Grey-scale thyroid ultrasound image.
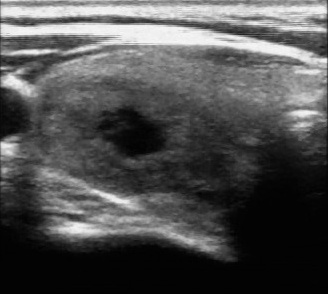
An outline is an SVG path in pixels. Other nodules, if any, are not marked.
Benign nodule (needle biopsy): M98 109L93 121L94 131L101 139L111 144V152L133 161L148 156L168 154L169 134L180 120L155 119L134 104L109 109Z.